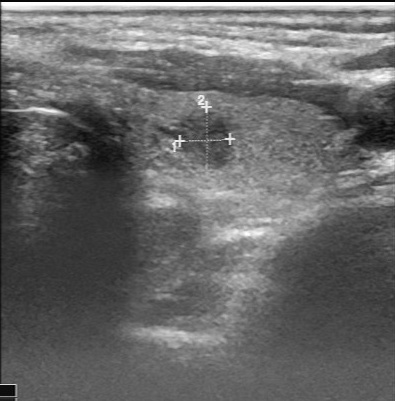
Still image from a thyroid ultrasound examination.
Calipers are visible.
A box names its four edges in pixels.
Location: left=176, top=107, right=235, bottom=174
Cytology: malignant